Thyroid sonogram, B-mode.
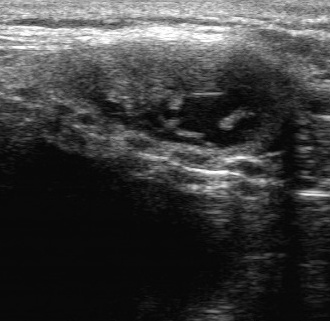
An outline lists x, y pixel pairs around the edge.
Biopsy-proven benign nodule at [39, 78, 39, 89, 52, 107, 103, 138, 179, 164, 270, 179, 295, 156, 303, 112, 298, 76, 290, 65, 241, 45, 188, 38, 71, 39, 57, 46].